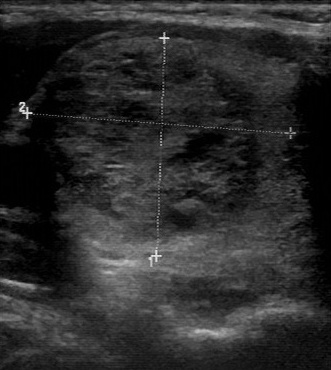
B-mode thyroid ultrasound.
Calipers are visible.
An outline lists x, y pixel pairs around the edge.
A nodule is marked at [28, 100, 23, 124, 32, 166, 57, 209, 79, 226, 114, 239, 164, 240, 209, 234, 252, 215, 265, 136, 252, 90, 235, 78, 168, 50, 137, 47, 72, 66]. Its width is about three quarters of the image's. Benign on needle biopsy.